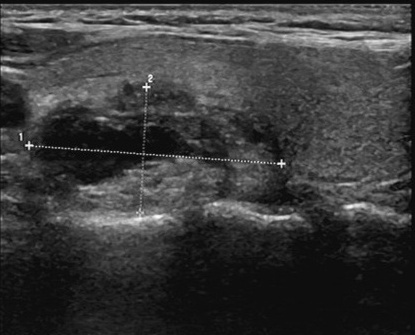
Neck ultrasound showing the thyroid, grey scale.
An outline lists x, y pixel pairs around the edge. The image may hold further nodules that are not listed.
{"nodules": [{"outline": [27, 124, 28, 150, 45, 179, 93, 214, 191, 216, 258, 191, 281, 165, 264, 124, 226, 96, 201, 87, 85, 85, 33, 107]}], "biopsy": "benign"}